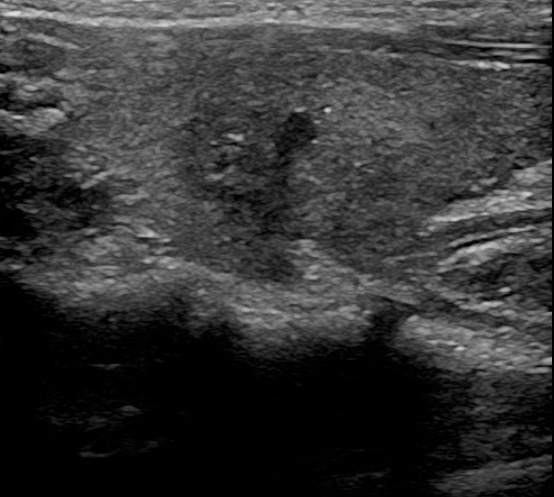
Grey-scale thyroid ultrasound image.
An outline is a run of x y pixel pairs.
Location: 214 87 200 104 191 146 190 174 201 195 222 211 251 222 290 222 305 210 320 166 321 126 312 106 294 91 268 84 235 82
Cytology: malignant